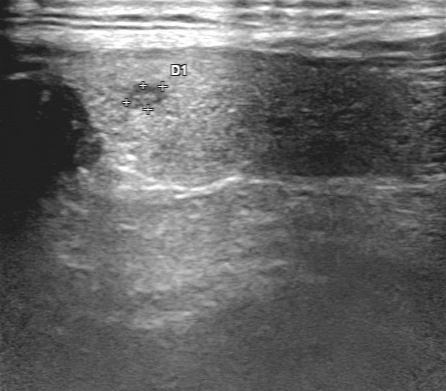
Still image from a thyroid ultrasound examination.
Calipers have been placed.
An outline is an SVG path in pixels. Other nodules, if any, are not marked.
A small thyroid nodule at M123 93L124 104L134 111H155L162 103V93L154 84H141Z, recorded as benign.